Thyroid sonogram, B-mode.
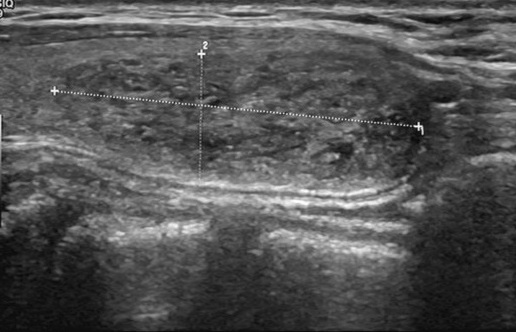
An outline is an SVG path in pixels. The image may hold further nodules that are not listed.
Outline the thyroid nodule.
M474 137L470 94L457 70L384 43L86 49L54 65L45 86L59 131L95 166L209 196L282 203L411 196L442 178Z
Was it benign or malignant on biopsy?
Biopsy result: benign.